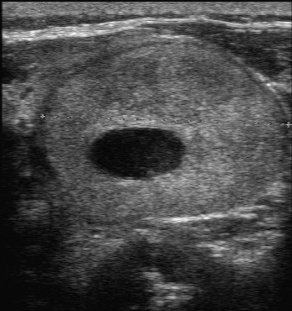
Neck ultrasound showing the thyroid, grey scale.
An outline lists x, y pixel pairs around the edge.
Findings: There is a thyroid nodule at [282, 110, 256, 77, 212, 46, 158, 42, 119, 48, 82, 65, 54, 87, 36, 128, 37, 179, 49, 209, 69, 224, 198, 223, 250, 206, 272, 189, 288, 160].
Cytology: benign.